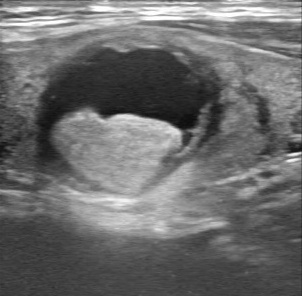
Thyroid sonogram, B-mode.
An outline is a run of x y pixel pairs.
Findings: There is a thyroid nodule at 32 98 33 153 62 181 117 202 140 205 194 196 266 170 280 151 277 108 258 70 165 37 116 34 85 41 50 60.
Cytology: benign.